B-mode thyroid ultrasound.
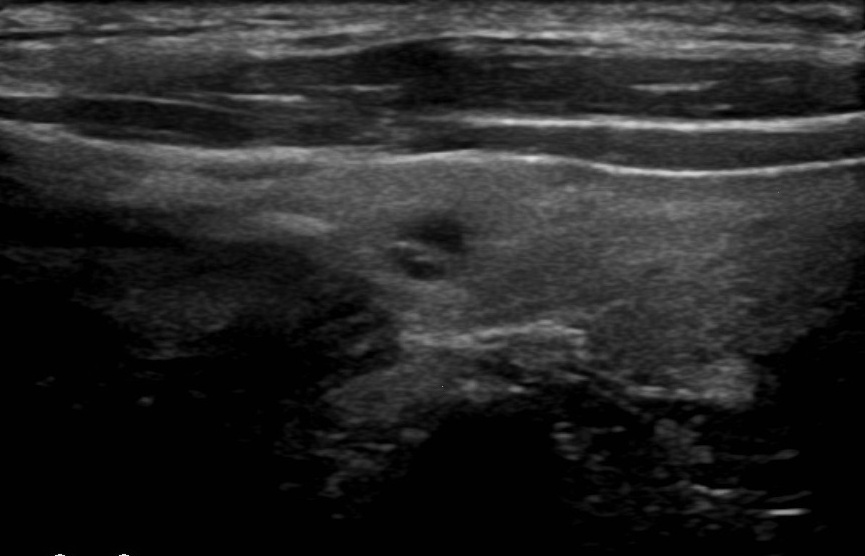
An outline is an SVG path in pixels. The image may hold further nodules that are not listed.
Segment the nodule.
M404 209L395 216L383 243L388 258L397 271L410 281L430 287H450L471 267L470 233L458 212L435 204L420 203Z
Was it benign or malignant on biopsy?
Benign.